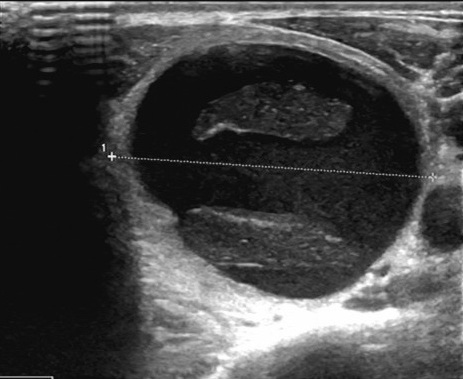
Still image from a thyroid ultrasound examination.
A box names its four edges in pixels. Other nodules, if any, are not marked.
A nodule is marked at left=117, top=43, right=429, bottom=299. Its width is about two thirds of the image's. Benign on needle biopsy.